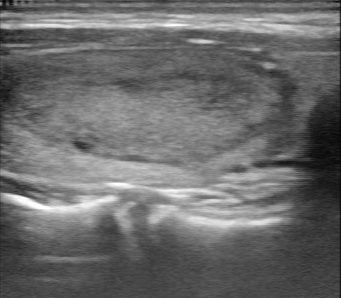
B-mode thyroid ultrasound.
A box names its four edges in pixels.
A nodule is marked at left=25, top=42, right=297, bottom=163. Benign on needle biopsy.